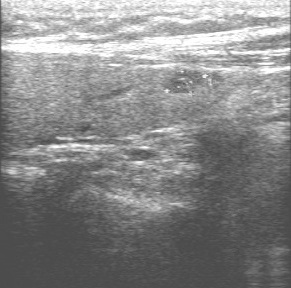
Still image from a thyroid ultrasound examination.
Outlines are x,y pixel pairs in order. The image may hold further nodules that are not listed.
Finding: A focal thyroid nodule is seen at [206,78,201,71,178,72,167,77,164,88,166,91,174,95,194,95,200,89].
Diagnosis on record: benign.